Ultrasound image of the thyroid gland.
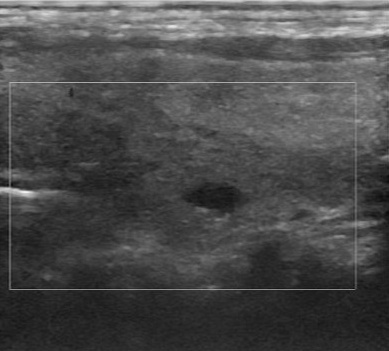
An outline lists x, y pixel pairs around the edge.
nodule: [181, 192, 182, 200, 194, 207, 217, 209, 218, 210, 213, 215, 220, 217, 226, 214, 233, 213, 242, 205, 243, 194, 237, 187, 227, 182, 212, 181, 206, 178, 194, 183]
biopsy: benign